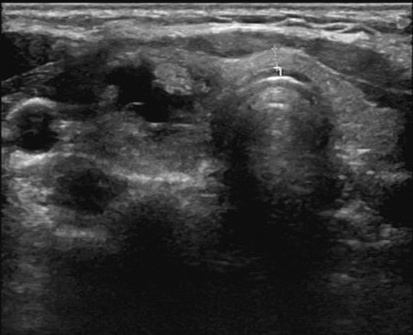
Grey-scale thyroid ultrasound image.
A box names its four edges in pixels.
Nodule: left=28, top=46, right=225, bottom=160
Biopsy result: benign